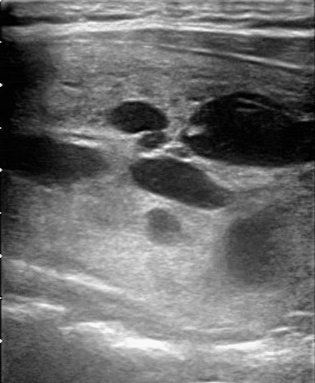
Neck ultrasound showing the thyroid, grey scale.
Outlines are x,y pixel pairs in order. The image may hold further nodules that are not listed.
There is a thyroid nodule at [0,59,0,204,232,295,289,297,315,280,315,88,286,74,110,52]. Needle biopsy: benign.